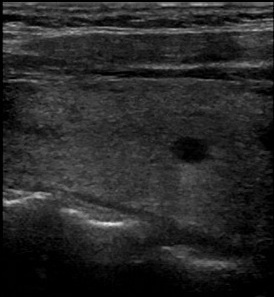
B-mode ultrasound of the thyroid.
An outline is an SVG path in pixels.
Findings: Thyroid nodule: M171 144V156L183 164L206 162L209 150L206 140L194 135H178Z.
Cytology: benign.